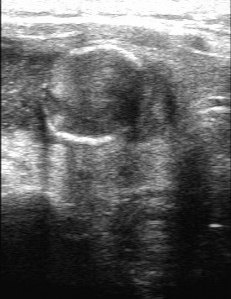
B-mode ultrasound of the thyroid.
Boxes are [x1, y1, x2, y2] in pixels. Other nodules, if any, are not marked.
{"nodules": [{"box": [2, 33, 202, 150]}], "biopsy": "malignant"}